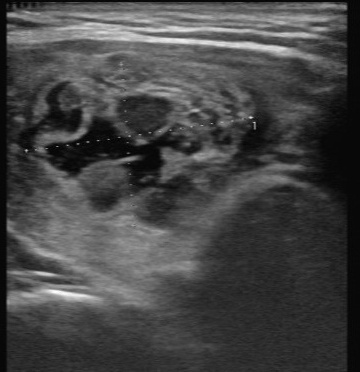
Still image from a thyroid ultrasound examination.
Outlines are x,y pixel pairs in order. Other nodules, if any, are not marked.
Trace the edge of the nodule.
[43,75,17,122,20,167,31,184,100,225,144,228,178,220,226,178,256,123,257,83,232,62,117,51,73,59]
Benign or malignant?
Benign.